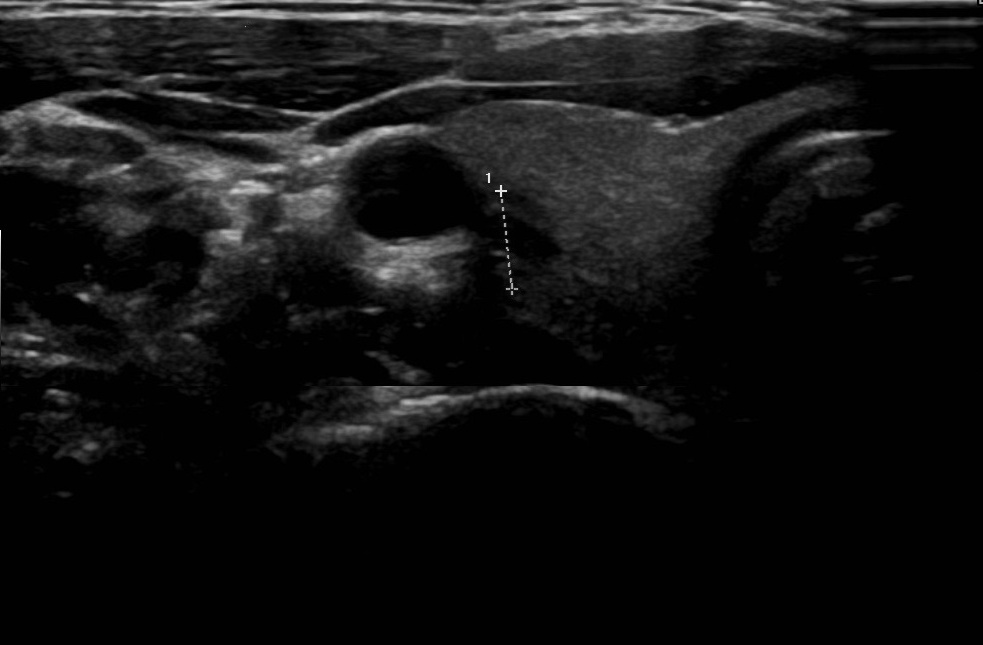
B-mode ultrasound of the thyroid.
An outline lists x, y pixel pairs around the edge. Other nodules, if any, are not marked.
{"nodules": [{"outline": [499, 192, 490, 201, 490, 233, 498, 249, 516, 259, 545, 266, 559, 264, 563, 235, 543, 198, 509, 188]}], "recorded_diagnosis": "malignant"}